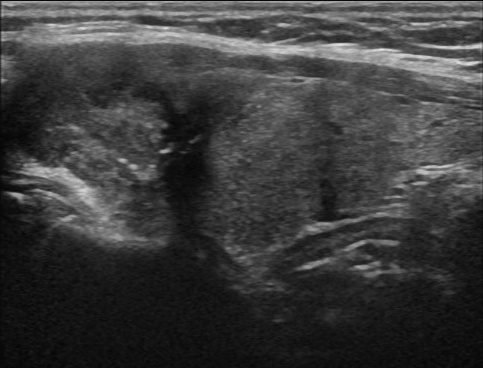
B-mode ultrasound of the thyroid.
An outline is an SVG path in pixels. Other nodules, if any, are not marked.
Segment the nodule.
M33 113L32 132L38 155L58 176L76 185L153 202L191 199L201 190L213 145L210 118L185 104L178 91L129 82L49 90Z
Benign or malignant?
Needle biopsy: malignant.